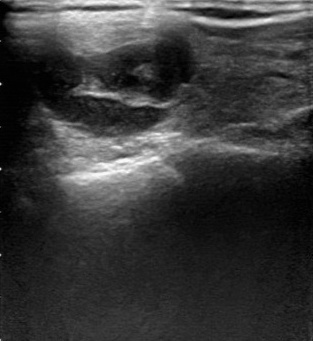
Still image from a thyroid ultrasound examination.
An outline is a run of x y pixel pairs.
Thyroid nodule: 197 58 179 33 166 29 158 31 151 41 77 55 40 45 28 56 32 85 48 117 88 133 119 137 145 131 165 117 175 98 194 79. It was benign on biopsy.